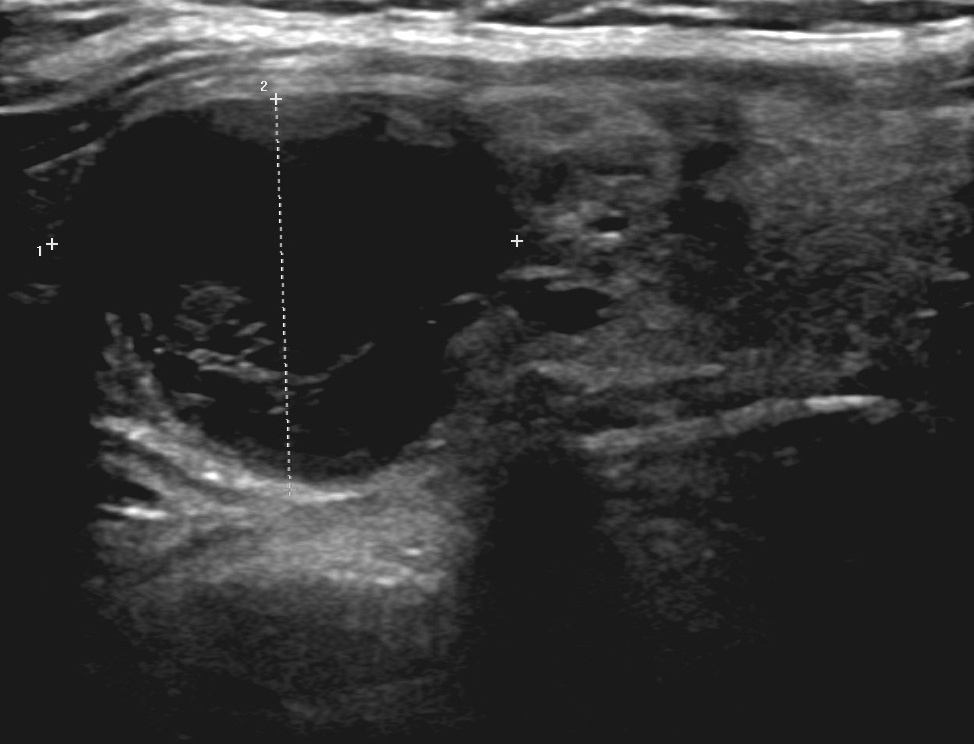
B-mode thyroid ultrasound.
Calipers have been placed.
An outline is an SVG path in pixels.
Findings: A focal thyroid nodule is seen at M145 104L99 139L56 253L69 296L118 368L190 440L278 482L360 486L417 463L456 423L499 341L521 216L517 157L498 128L378 93Z.
Cytology: benign.